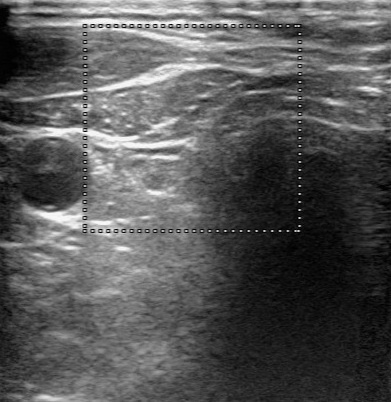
Still image from a thyroid ultrasound examination.
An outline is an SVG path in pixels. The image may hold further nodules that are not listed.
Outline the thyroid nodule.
M229 66L187 69L162 79L111 88L100 95L87 127L93 151L119 192L166 194L189 178L206 156L221 118L239 92L242 80Z
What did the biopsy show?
Malignant.